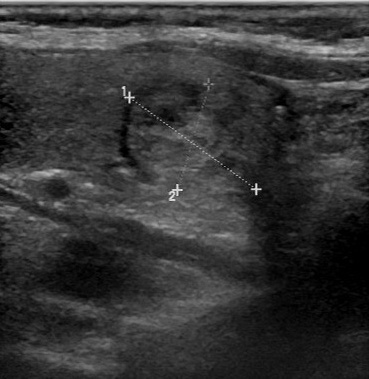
Thyroid sonogram, B-mode.
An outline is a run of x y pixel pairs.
Finding: A focal thyroid nodule is seen at 132 89 126 98 117 149 120 161 143 186 152 190 241 194 250 189 261 164 266 122 261 109 246 93 228 86 177 78 151 78.
Biopsy outcome: benign.